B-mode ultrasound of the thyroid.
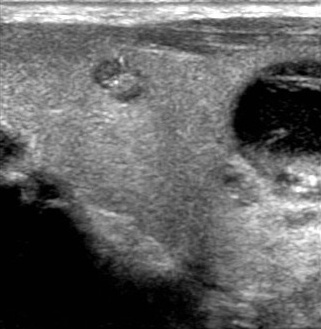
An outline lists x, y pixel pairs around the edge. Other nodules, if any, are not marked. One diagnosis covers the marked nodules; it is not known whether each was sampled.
nodule 1: [132, 46, 120, 48, 102, 57, 92, 66, 90, 70, 90, 78, 112, 102, 122, 106, 132, 106, 144, 100, 149, 94, 152, 84, 152, 66, 144, 53]
nodule 2: [304, 54, 264, 64, 238, 82, 225, 103, 215, 139, 220, 179, 229, 194, 257, 214, 292, 229, 311, 228, 321, 222, 321, 61]
diagnosis: benign (for the image as a whole)